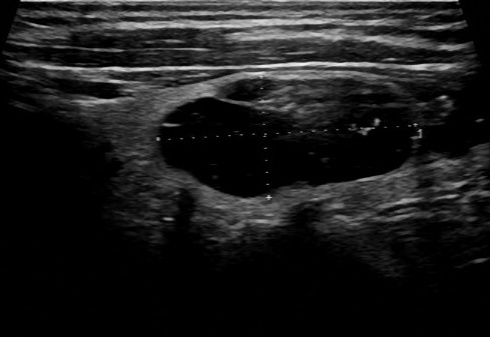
Neck ultrasound showing the thyroid, grey scale.
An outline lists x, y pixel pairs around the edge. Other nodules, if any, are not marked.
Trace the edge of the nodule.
[158, 137, 166, 165, 180, 177, 233, 202, 267, 201, 395, 174, 413, 160, 417, 116, 403, 92, 379, 80, 322, 74, 236, 75, 204, 82, 181, 97, 163, 117]
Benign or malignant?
Benign.